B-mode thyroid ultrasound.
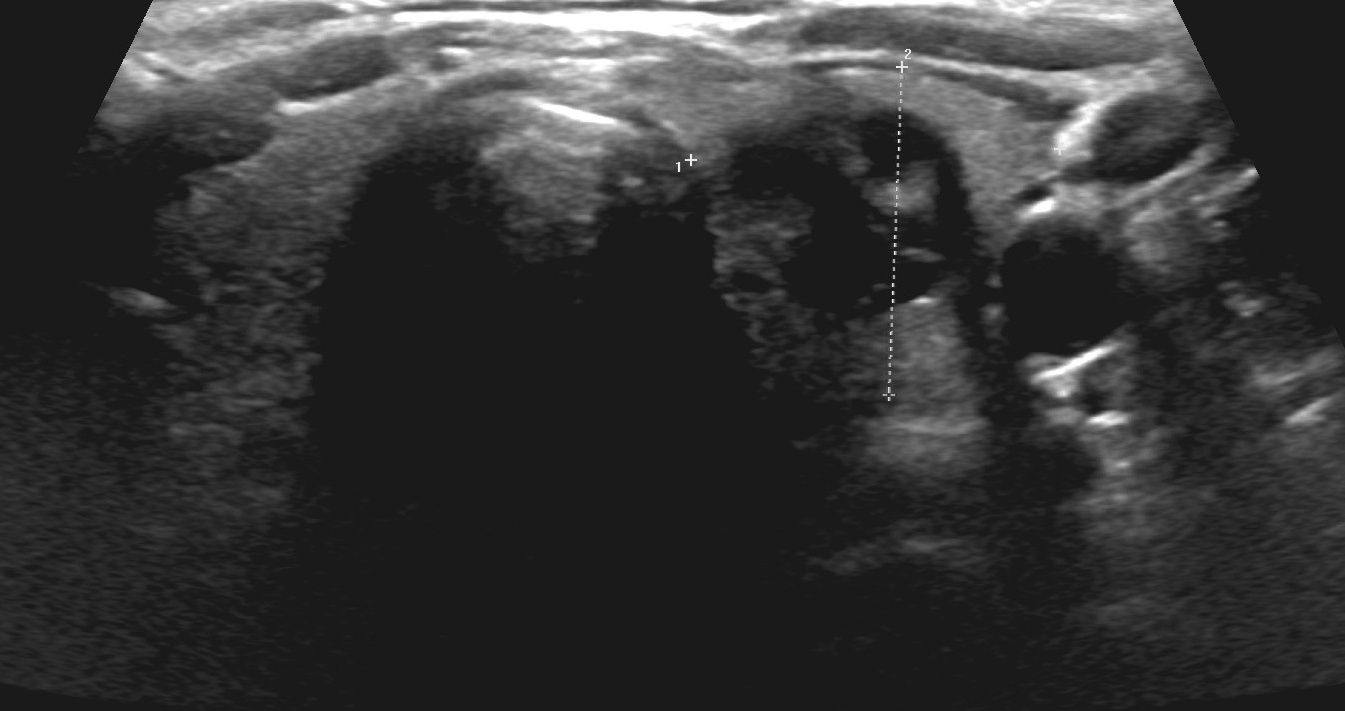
Calipers are visible.
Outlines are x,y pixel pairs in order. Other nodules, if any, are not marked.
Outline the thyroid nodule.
[699,122,686,153,698,223,719,263,749,293,824,316,867,319,938,299,985,257,991,238,953,129,919,109,858,86,810,81,740,99]
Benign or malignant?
Benign.